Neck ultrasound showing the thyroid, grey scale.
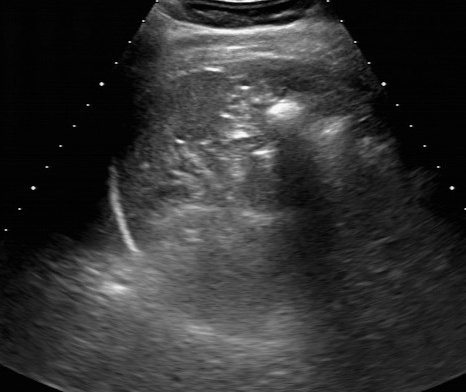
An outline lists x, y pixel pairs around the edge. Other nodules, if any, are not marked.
{"nodules": [{"outline": [104, 133, 103, 197, 119, 243, 145, 267, 190, 285, 265, 286, 360, 265, 415, 233, 441, 198, 435, 166, 391, 91, 355, 66, 310, 53, 227, 51, 146, 67]}], "biopsy": "benign"}